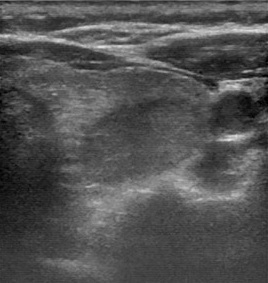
Still image from a thyroid ultrasound examination.
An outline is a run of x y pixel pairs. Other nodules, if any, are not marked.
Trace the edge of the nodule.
210 112 182 93 162 93 135 99 87 118 80 124 73 142 73 163 87 182 103 189 130 188 171 174 209 149 214 136 214 120
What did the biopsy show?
Biopsy result: benign.